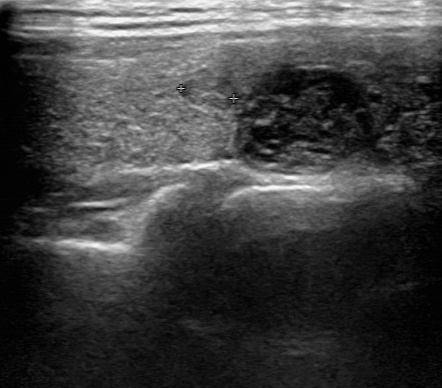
Neck ultrasound showing the thyroid, grey scale.
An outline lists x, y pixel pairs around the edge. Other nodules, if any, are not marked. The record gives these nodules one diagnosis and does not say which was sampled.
{"nodules": [{"outline": [442, 178, 442, 47, 402, 48, 361, 71, 277, 61, 240, 91, 223, 75, 204, 71, 178, 87, 182, 98, 202, 107, 234, 108, 234, 149, 240, 160, 323, 179, 345, 167, 351, 156, 370, 151, 384, 169], "may_hold_touching_nodules": true}], "recorded_diagnosis": "benign"}